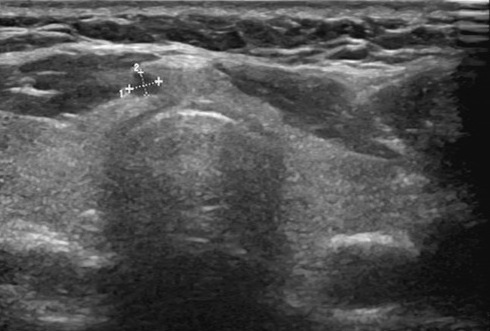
Thyroid sonogram, B-mode.
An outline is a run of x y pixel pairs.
Finding: Thyroid nodule: 131 71 130 78 126 89 127 92 135 97 162 94 163 87 161 80 154 72 144 69.
Diagnosis on record: malignant.